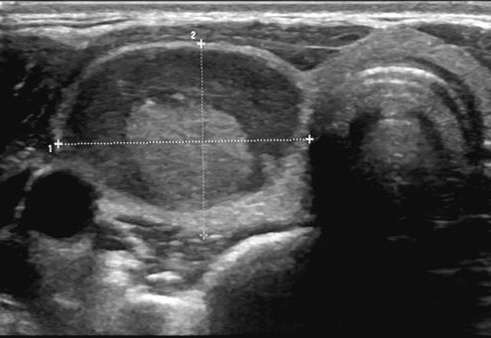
Grey-scale thyroid ultrasound image.
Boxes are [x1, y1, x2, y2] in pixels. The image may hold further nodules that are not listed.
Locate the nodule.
[62, 44, 307, 216]
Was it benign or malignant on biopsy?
Benign.